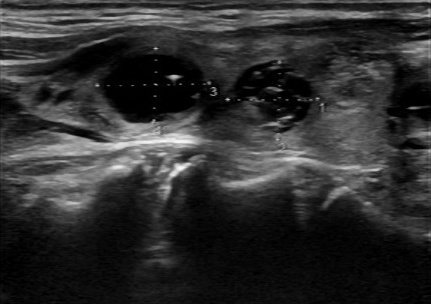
Grey-scale thyroid ultrasound image.
Calipers have been placed.
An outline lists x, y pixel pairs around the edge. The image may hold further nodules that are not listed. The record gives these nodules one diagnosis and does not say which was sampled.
nodule: [92, 81, 99, 99, 132, 125, 177, 124, 200, 112, 194, 121, 201, 128, 222, 115, 255, 132, 279, 135, 301, 126, 319, 102, 313, 80, 287, 57, 248, 66, 228, 89, 215, 77, 205, 80, 188, 54, 161, 44, 142, 44, 120, 53] (lobed; may hold touching nodules)
diagnosis: benign (for the image as a whole)